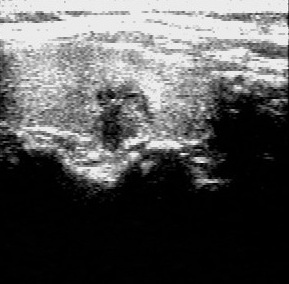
Neck ultrasound showing the thyroid, grey scale.
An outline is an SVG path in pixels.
Thyroid nodule: M141 86L129 82H123L106 86L96 92L93 105L96 119V133L100 143L107 150H117L138 140L148 132L150 125V110L147 97Z. It was malignant on biopsy.